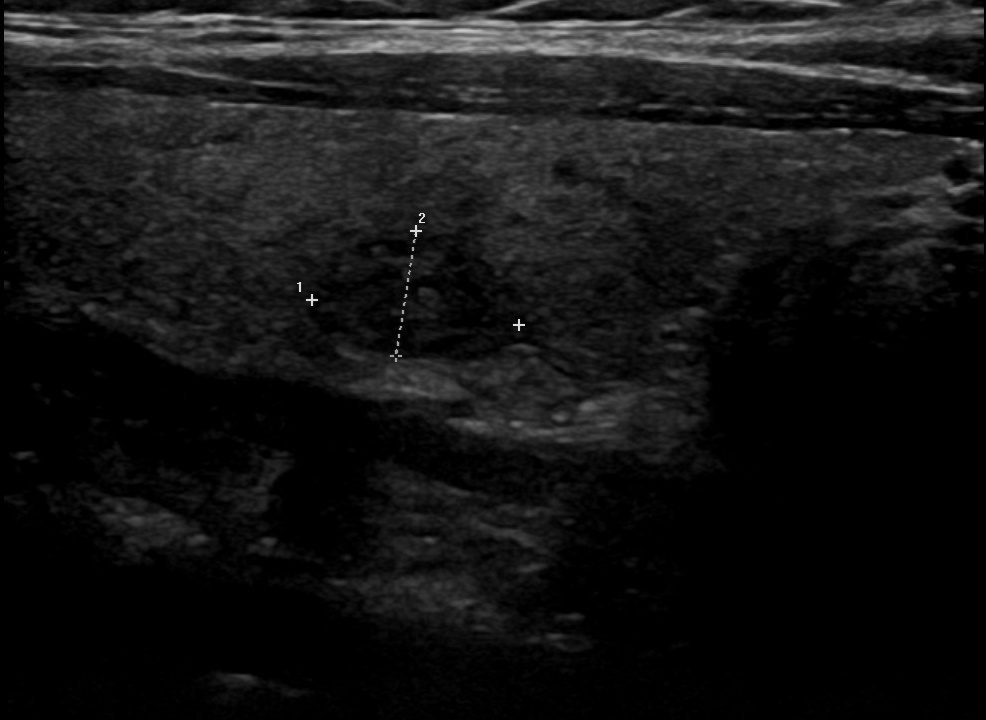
B-mode ultrasound of the thyroid.
Calipers are visible.
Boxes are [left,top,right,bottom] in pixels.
Biopsy-proven benign nodule at [302,224,517,364].